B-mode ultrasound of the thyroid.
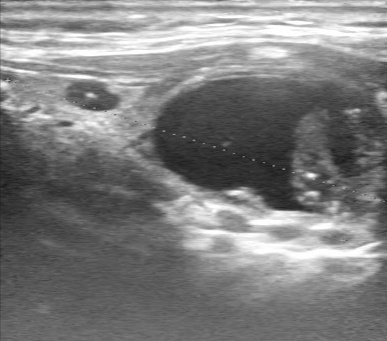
Calipers are visible.
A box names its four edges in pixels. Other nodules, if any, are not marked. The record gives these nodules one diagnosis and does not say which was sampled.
Finding: There are two marked nodules (left to right): left=62, top=82, right=123, bottom=115; left=148, top=66, right=387, bottom=225.
Diagnosis on record: benign, recorded for the image as a whole.